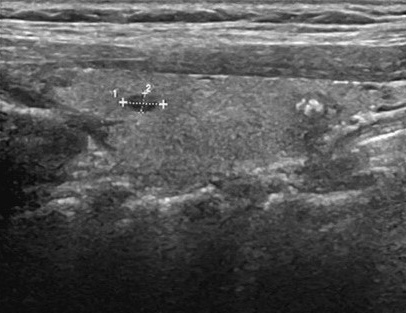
Neck ultrasound showing the thyroid, grey scale.
Calipers have been placed.
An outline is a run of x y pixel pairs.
Location: 126 97 127 105 134 111 153 112 160 104 153 94 145 92 132 94
Diagnosis: benign